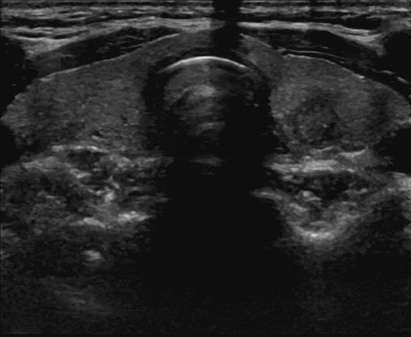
B-mode thyroid ultrasound.
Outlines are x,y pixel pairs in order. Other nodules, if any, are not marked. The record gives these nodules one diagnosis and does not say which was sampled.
Ultrasound: There are two marked nodules (left to right): [210,26,208,35,208,48,223,54,240,54,245,45,243,31,234,23,221,23]; [273,112,271,120,273,146,285,162,302,166,318,160,356,155,369,145,348,127,343,117,341,99,322,87,306,84,291,97,284,107].
Diagnosis: malignant, recorded for the image as a whole.